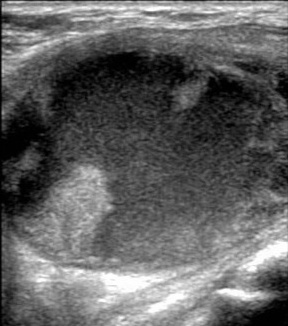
Grey-scale thyroid ultrasound image.
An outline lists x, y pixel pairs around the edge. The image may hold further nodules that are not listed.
Nodule: [0, 111, 0, 212, 48, 254, 112, 270, 176, 271, 251, 246, 288, 219, 288, 71, 252, 52, 192, 42, 90, 41, 20, 82]
Biopsy result: benign